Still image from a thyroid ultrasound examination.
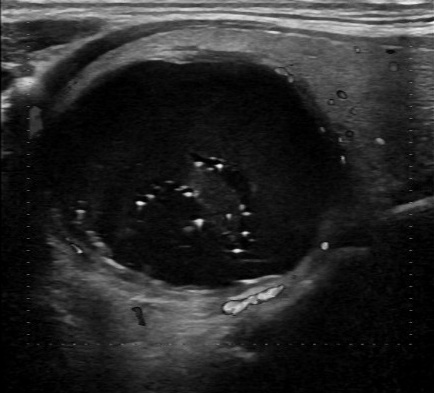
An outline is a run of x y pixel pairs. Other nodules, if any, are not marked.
Location: 271 67 235 58 143 59 90 78 51 121 47 175 60 223 81 243 161 284 214 288 295 267 325 227 336 177 319 113
Cytology: benign